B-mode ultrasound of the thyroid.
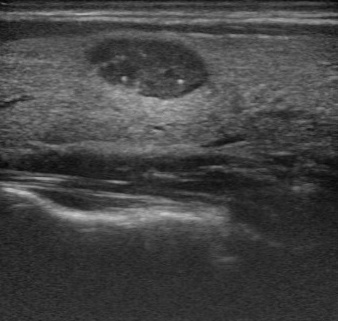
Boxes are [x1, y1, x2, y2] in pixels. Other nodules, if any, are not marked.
{"nodules": [{"box": [84, 34, 210, 100]}], "biopsy": "malignant"}